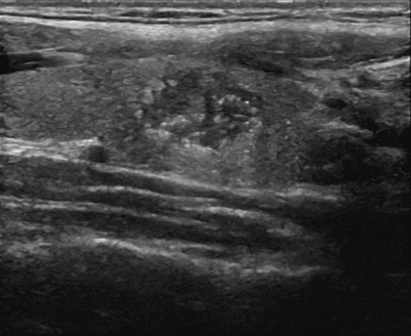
B-mode ultrasound of the thyroid.
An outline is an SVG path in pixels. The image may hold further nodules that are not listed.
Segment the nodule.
M137 92L130 114L137 134L155 155L166 159L220 160L248 153L265 125V101L258 91L221 68L164 61L146 78Z
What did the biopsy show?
Malignant.